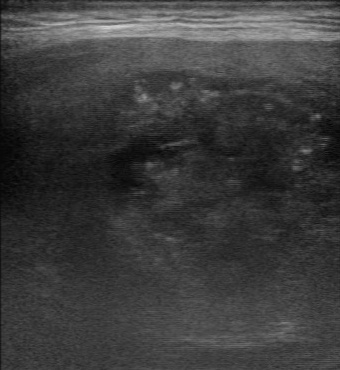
Grey-scale thyroid ultrasound image.
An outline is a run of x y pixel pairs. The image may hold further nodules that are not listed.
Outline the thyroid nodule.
125 75 98 122 101 182 116 220 171 295 204 310 274 314 302 298 340 261 338 85 276 74 208 76 196 68
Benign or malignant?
Cytology from needle biopsy was malignant.